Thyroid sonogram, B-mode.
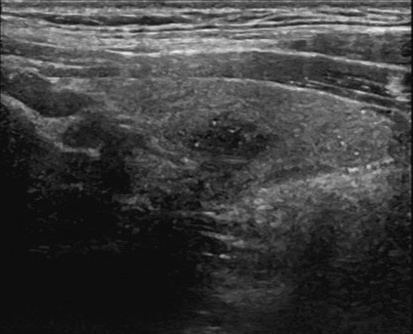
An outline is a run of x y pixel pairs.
Malignant nodule (needle biopsy): 175 135 187 149 197 154 222 156 238 160 259 157 271 149 274 138 270 130 259 121 231 111 201 111 191 115 177 128. It spans about a quarter of the image width.